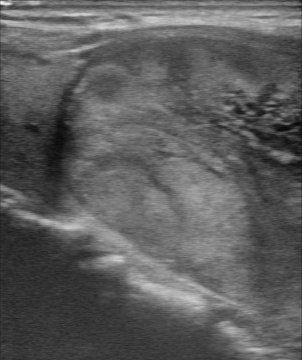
Thyroid sonogram, B-mode.
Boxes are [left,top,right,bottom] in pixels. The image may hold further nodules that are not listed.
Finding: A nodule is marked at [48,37,302,333].
Biopsy outcome: malignant.